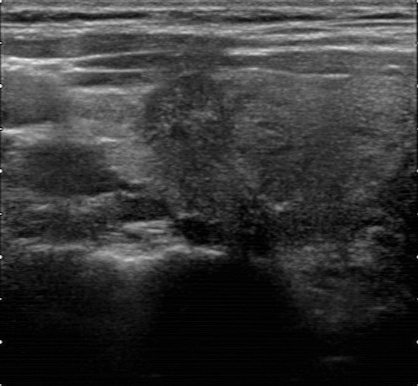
Neck ultrasound showing the thyroid, grey scale.
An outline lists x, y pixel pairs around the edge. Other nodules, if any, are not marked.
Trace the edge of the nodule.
[198, 72, 179, 76, 162, 88, 148, 103, 143, 116, 143, 136, 149, 149, 169, 166, 195, 177, 208, 173, 220, 161, 229, 147, 231, 137, 230, 112, 221, 87, 215, 78]
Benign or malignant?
Needle biopsy: malignant.